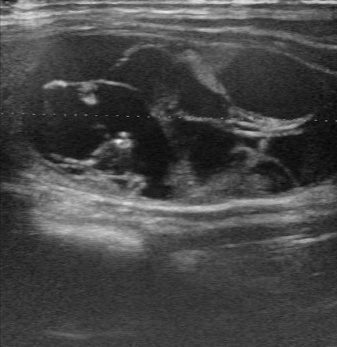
Neck ultrasound showing the thyroid, grey scale.
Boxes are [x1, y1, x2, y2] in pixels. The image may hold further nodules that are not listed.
{"nodules": [{"box": [21, 36, 337, 206]}], "biopsy": "benign"}